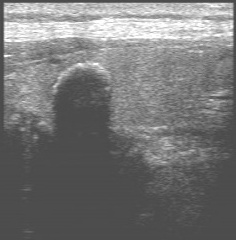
B-mode ultrasound of the thyroid.
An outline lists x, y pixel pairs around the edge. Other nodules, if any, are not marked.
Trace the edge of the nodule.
[55, 78, 54, 85, 58, 96, 61, 100, 71, 104, 80, 106, 96, 106, 107, 101, 111, 95, 110, 69, 106, 65, 101, 63, 74, 63, 63, 69]
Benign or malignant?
Benign.